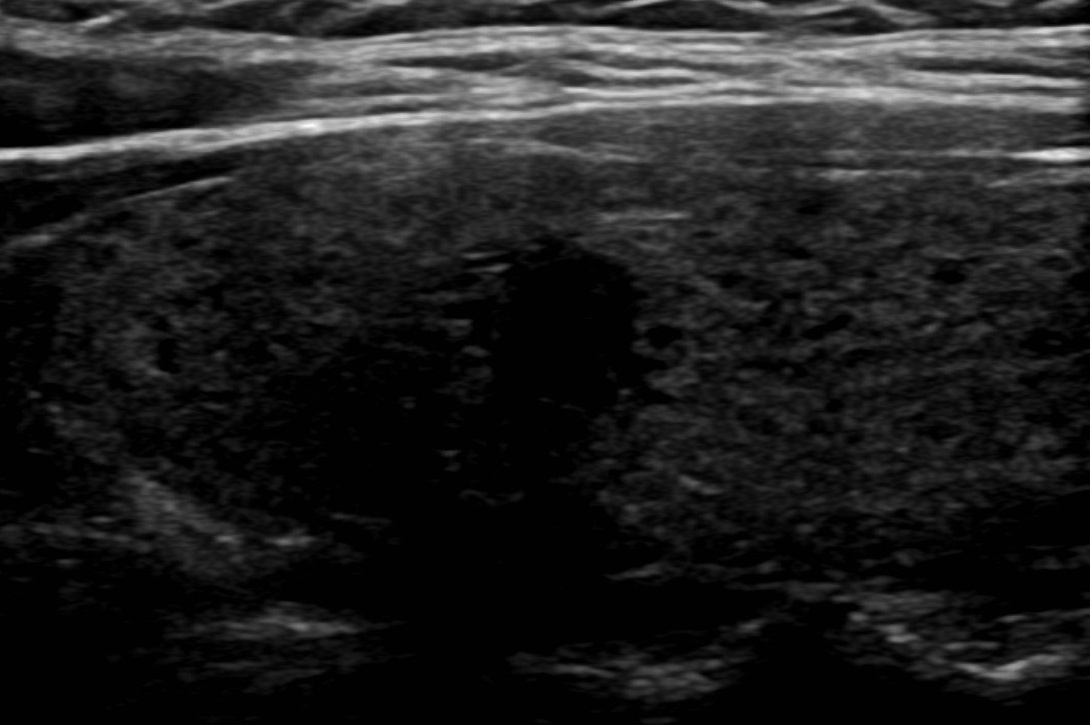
Still image from a thyroid ultrasound examination.
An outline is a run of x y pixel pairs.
Ultrasound: A focal thyroid nodule is seen at 416 283 433 346 485 394 555 440 634 421 664 370 621 284 621 268 581 244 521 224 456 249.
Biopsy: malignant.